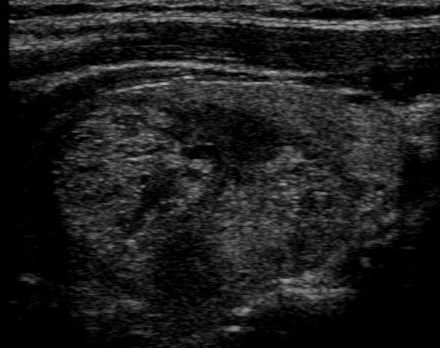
B-mode ultrasound of the thyroid.
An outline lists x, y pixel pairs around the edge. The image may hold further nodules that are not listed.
{"nodules": [{"outline": [346, 150, 277, 99, 223, 77, 118, 85, 83, 98, 58, 140, 53, 175, 62, 247, 88, 278, 150, 301, 207, 300, 256, 289, 314, 251, 340, 222, 351, 200]}], "biopsy": "benign"}